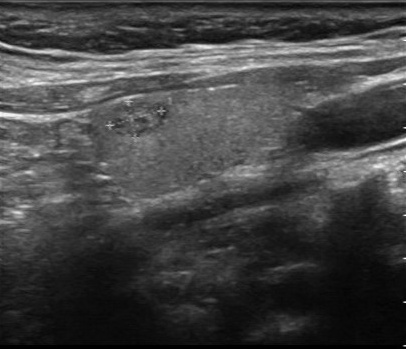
Thyroid sonogram, B-mode.
Calipers are visible.
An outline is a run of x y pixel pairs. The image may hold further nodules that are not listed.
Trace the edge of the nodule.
170 104 158 100 153 100 145 96 135 96 132 98 122 100 111 111 112 128 116 133 124 137 138 138 148 136 157 131 166 122 170 113
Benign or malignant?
Needle biopsy: benign.